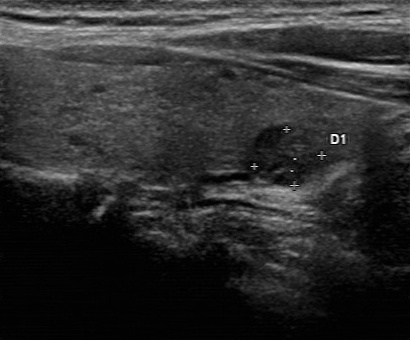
Grey-scale thyroid ultrasound image.
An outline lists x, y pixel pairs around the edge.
Benign nodule (needle biopsy): [249, 147, 249, 161, 256, 176, 265, 183, 281, 188, 316, 182, 331, 174, 336, 165, 336, 158, 332, 148, 322, 137, 313, 131, 300, 129, 291, 125, 277, 124, 268, 127, 256, 135].